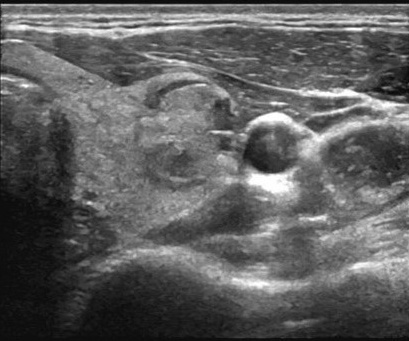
Thyroid sonogram, B-mode.
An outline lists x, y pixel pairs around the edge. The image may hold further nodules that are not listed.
{"nodules": [{"outline": [150, 80, 139, 102, 131, 137, 138, 155, 133, 169, 134, 177, 169, 192, 187, 193, 206, 187, 216, 176, 218, 167, 213, 160, 223, 154, 233, 136, 235, 112, 230, 96, 218, 92, 205, 79]}], "biopsy": "benign"}